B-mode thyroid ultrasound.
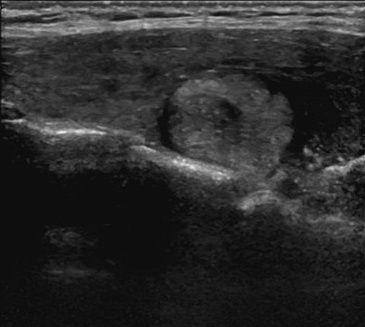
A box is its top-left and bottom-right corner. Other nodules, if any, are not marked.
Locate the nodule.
(154, 36), (365, 222)
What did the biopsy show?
Cytology from needle biopsy was malignant.